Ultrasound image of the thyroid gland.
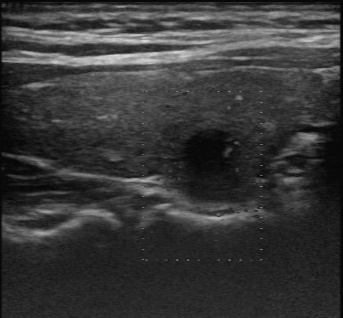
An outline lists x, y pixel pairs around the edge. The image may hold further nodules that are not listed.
{"nodules": [{"outline": [178, 123, 162, 143, 163, 180, 170, 191, 193, 201, 225, 205, 242, 202, 257, 193, 263, 180, 263, 146, 258, 136, 247, 125, 240, 121, 212, 117]}], "biopsy": "benign"}